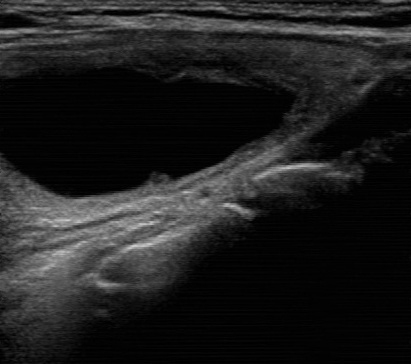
Neck ultrasound showing the thyroid, grey scale.
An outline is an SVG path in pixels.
Finding: A focal thyroid nodule is seen at M0 156L31 184L62 195L158 187L287 132L314 105L315 82L295 67L193 45L22 47L0 68Z. Its width is about three quarters of the image's.
Biopsy outcome: benign.